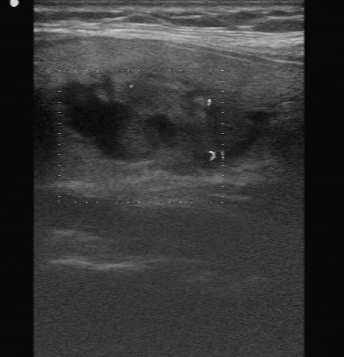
Still image from a thyroid ultrasound examination.
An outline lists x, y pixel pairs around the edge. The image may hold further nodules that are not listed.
{"nodules": [{"outline": [60, 99, 66, 124, 100, 151, 151, 168, 218, 171, 238, 160, 254, 142, 252, 113, 242, 95, 187, 78, 154, 74, 82, 77, 68, 85]}], "biopsy": "benign"}